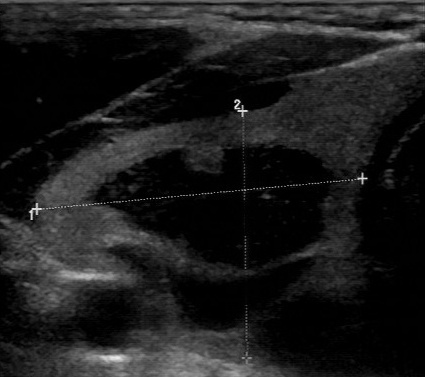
B-mode ultrasound of the thyroid.
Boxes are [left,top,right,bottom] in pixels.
Ultrasound: The nodule is at [65,137,347,344]. It spans about two thirds of the image width.
Biopsy: benign.